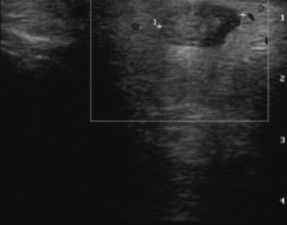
Still image from a thyroid ultrasound examination.
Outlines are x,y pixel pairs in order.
Findings: There is a thyroid nodule at [239,12,226,6,176,7,157,17,155,21,155,31,160,41,181,47,199,48,220,45,227,33,239,21].
Cytology: malignant.